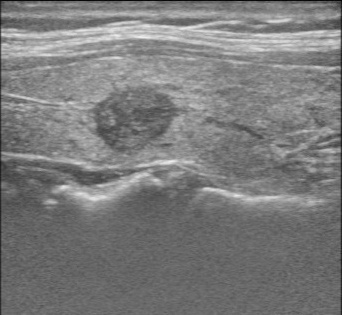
Neck ultrasound showing the thyroid, grey scale.
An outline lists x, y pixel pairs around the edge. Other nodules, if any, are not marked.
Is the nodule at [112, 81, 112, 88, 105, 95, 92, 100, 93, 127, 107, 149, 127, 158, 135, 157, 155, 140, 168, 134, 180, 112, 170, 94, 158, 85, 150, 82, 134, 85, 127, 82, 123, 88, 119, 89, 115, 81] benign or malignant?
Needle biopsy: malignant.